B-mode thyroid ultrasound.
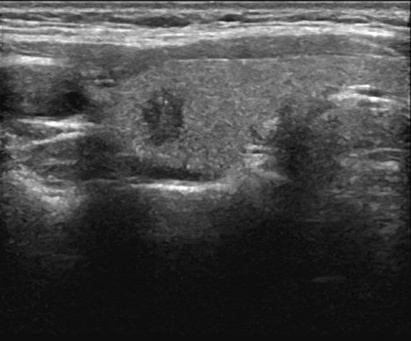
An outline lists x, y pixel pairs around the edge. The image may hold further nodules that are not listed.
{"nodules": [{"outline": [161, 84, 144, 93, 139, 107, 139, 115, 146, 131, 147, 140, 155, 147, 182, 137, 184, 125, 182, 107, 189, 98, 179, 96, 173, 89]}], "biopsy": "malignant"}